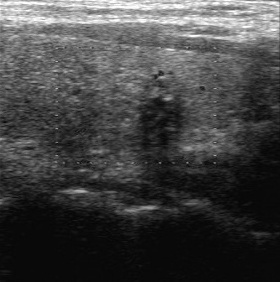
Thyroid sonogram, B-mode.
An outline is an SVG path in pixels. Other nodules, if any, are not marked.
Nodule: M167 66L151 71L134 101L133 110L137 116L129 133L123 136L122 147L139 171L157 173L174 163L181 150L187 119L184 99L187 89L180 76Z
Biopsy result: malignant